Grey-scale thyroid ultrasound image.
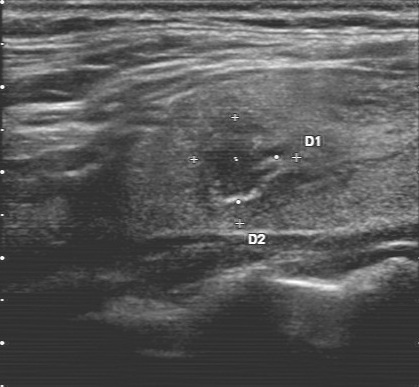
Calipers are visible.
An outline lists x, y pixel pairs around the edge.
Findings: A focal thyroid nodule is seen at [225, 117, 209, 124, 197, 137, 191, 150, 190, 166, 198, 198, 207, 211, 225, 224, 243, 227, 264, 218, 284, 198, 297, 173, 300, 148, 294, 136, 277, 123, 251, 116]. Its width is about a quarter of the image's.
Cytology: malignant.